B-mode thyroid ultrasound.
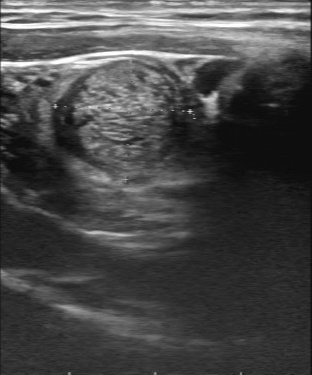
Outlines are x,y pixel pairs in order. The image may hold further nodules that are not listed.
Thyroid nodule: [135,52,107,58,72,79,52,104,50,134,68,160,103,174,123,189,143,190,152,187,177,162,202,127,204,105,179,71,153,55]. Malignant on needle biopsy.